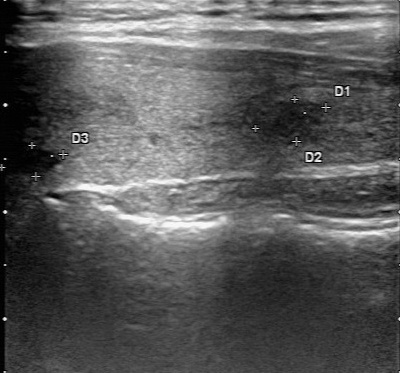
Thyroid sonogram, B-mode.
Calipers are visible.
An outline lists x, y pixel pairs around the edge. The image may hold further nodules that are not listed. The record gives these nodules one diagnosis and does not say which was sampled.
nodule 1: [0, 155, 0, 167, 9, 174, 14, 175, 45, 175, 55, 168, 58, 161, 50, 150, 42, 146, 3, 147]
nodule 2: [246, 106, 245, 122, 250, 132, 260, 137, 286, 143, 305, 142, 318, 138, 325, 128, 326, 112, 319, 98, 289, 92, 268, 92, 253, 96]
diagnosis: benign (for the image as a whole)